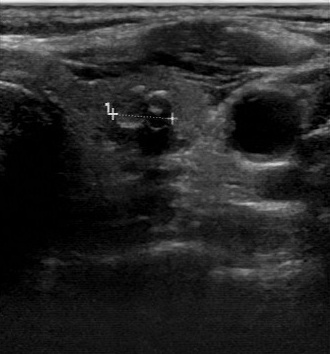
Grey-scale thyroid ultrasound image.
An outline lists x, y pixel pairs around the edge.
A focal thyroid nodule is seen at [91, 134, 96, 143, 111, 144, 114, 152, 132, 151, 139, 157, 147, 158, 184, 152, 194, 143, 196, 136, 189, 130, 178, 128, 172, 89, 151, 89, 146, 83, 136, 79, 127, 81, 114, 89, 107, 100, 100, 122]. It was malignant on biopsy.